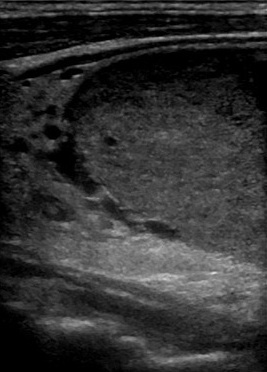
Neck ultrasound showing the thyroid, grey scale.
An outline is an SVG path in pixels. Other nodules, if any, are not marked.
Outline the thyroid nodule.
M2 103L0 183L28 211L110 242L182 251L267 276V45L188 43L52 67L15 86Z
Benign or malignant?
Benign.